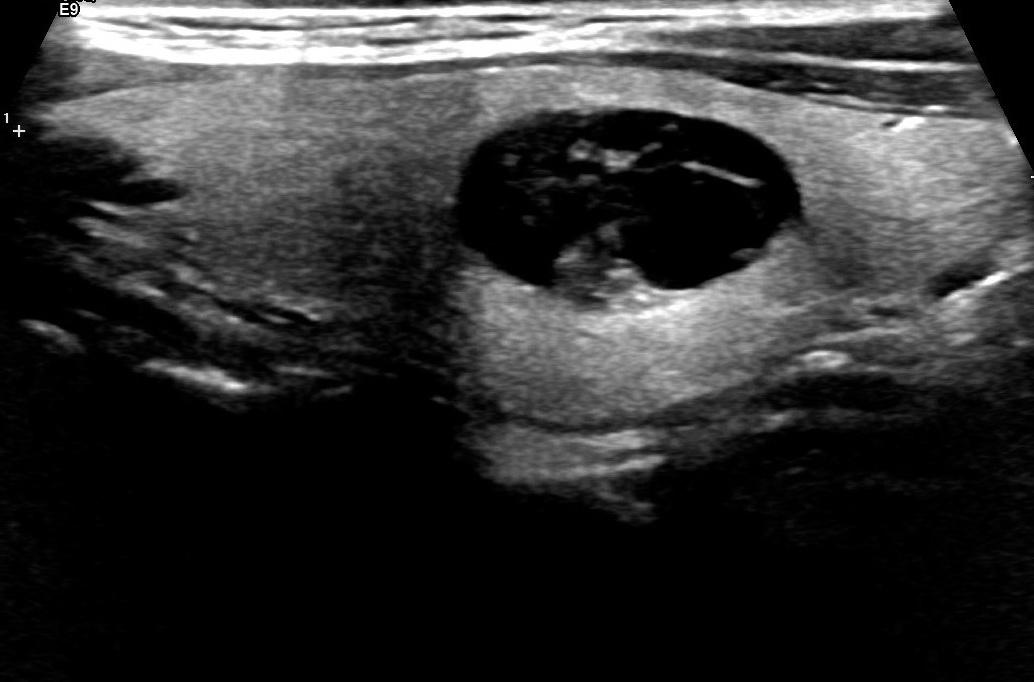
B-mode ultrasound of the thyroid.
Calipers have been placed.
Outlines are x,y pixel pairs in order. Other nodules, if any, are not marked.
Benign nodule (needle biopsy): [440,211,454,241,575,313,693,304,802,235,811,216,785,154,752,130,697,113,607,105,541,107,499,124,469,147]. Its width is about a third of the image's.